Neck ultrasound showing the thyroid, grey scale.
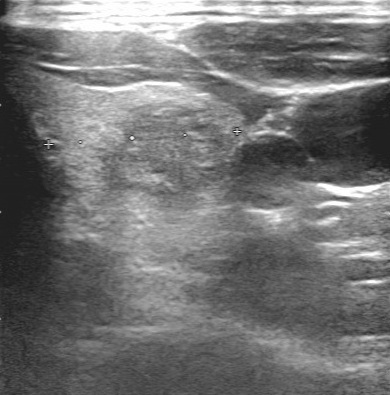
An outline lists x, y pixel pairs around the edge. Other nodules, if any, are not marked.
{"nodules": [{"outline": [122, 106, 119, 116, 106, 122, 94, 170, 100, 187, 114, 199, 147, 202, 150, 209, 169, 214, 190, 215, 206, 208, 208, 197, 223, 190, 231, 174, 239, 136, 221, 125, 210, 107, 169, 98]}], "biopsy": "malignant"}